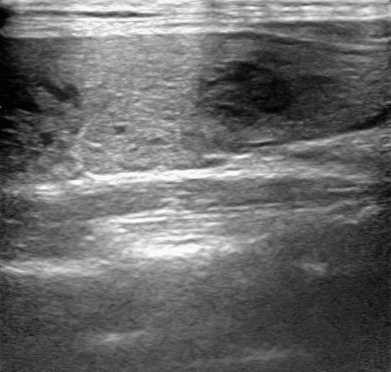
Thyroid sonogram, B-mode.
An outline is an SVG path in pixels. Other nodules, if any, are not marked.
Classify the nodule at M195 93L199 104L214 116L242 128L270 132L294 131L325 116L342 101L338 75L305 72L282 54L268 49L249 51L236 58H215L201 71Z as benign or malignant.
Benign.